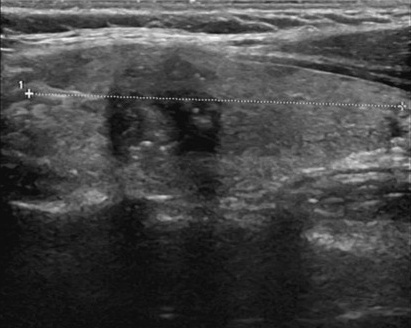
Grey-scale thyroid ultrasound image.
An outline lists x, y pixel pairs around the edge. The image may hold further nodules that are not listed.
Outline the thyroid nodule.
[181, 45, 141, 48, 112, 70, 102, 102, 102, 118, 93, 132, 97, 150, 110, 164, 103, 171, 122, 201, 183, 202, 220, 193, 224, 177, 219, 146, 225, 129, 220, 113, 233, 105, 214, 71, 187, 61]
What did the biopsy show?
Malignant.